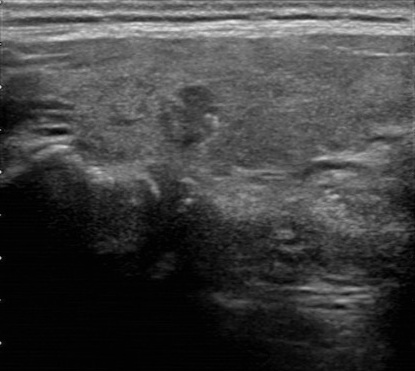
Grey-scale thyroid ultrasound image.
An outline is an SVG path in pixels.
A focal thyroid nodule is seen at M206 83H193L186 87L165 90L152 96L156 106L154 113L156 132L163 145L177 154L195 152L204 145L218 139L221 100L215 91Z. It was malignant on biopsy.